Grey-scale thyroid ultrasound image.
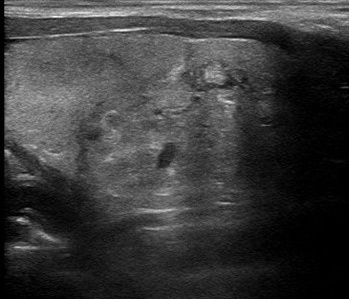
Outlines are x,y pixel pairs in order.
nodule: [278,78,217,55,119,85,102,94,74,129,78,151,72,173,89,191,129,199,275,196,280,170]
biopsy: benign